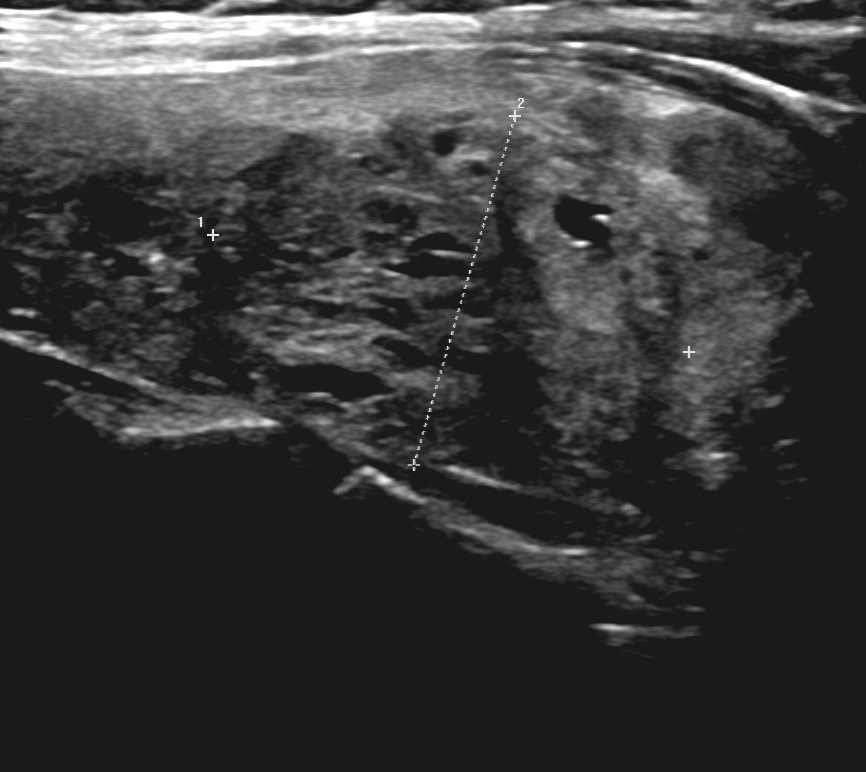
Grey-scale thyroid ultrasound image.
Calipers have been placed.
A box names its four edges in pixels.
Nodule: left=183, top=106, right=693, bottom=493
Biopsy result: benign